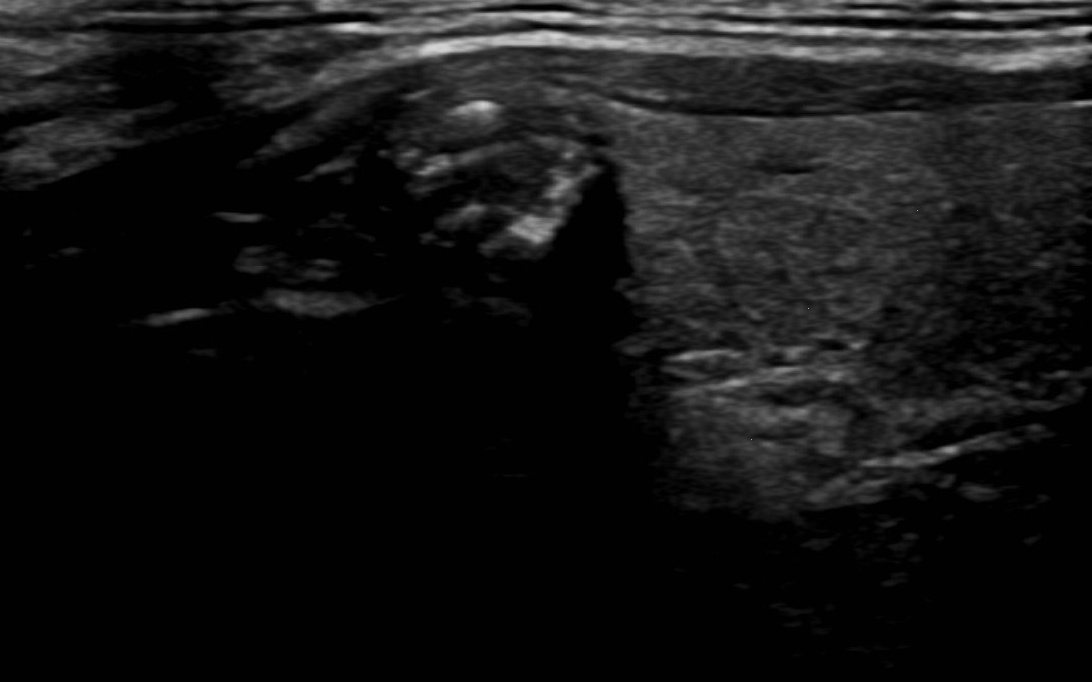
Neck ultrasound showing the thyroid, grey scale.
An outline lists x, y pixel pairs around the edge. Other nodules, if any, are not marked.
{"nodules": [{"outline": [606, 105, 586, 95, 501, 78, 399, 106, 366, 161, 368, 236, 437, 284, 490, 282, 555, 256, 598, 202, 611, 169]}], "biopsy": "malignant"}